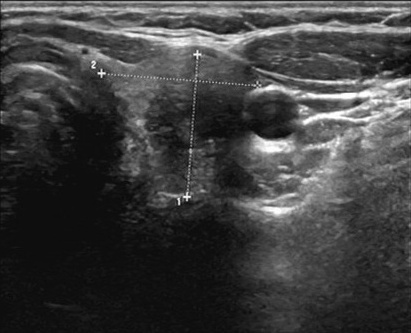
Still image from a thyroid ultrasound examination.
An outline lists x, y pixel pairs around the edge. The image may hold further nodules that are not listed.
{"nodules": [{"outline": [257, 70, 235, 60, 217, 60, 217, 50, 190, 46, 178, 68, 154, 77, 156, 83, 148, 87, 136, 128, 148, 176, 145, 208, 162, 211, 198, 204, 211, 194, 232, 143, 245, 135, 244, 108, 249, 90, 257, 81]}], "biopsy": "malignant"}